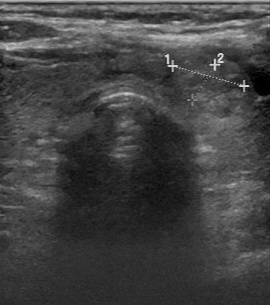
B-mode thyroid ultrasound.
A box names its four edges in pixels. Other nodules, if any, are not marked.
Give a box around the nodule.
left=171, top=55, right=245, bottom=116
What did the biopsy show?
Needle biopsy: benign.